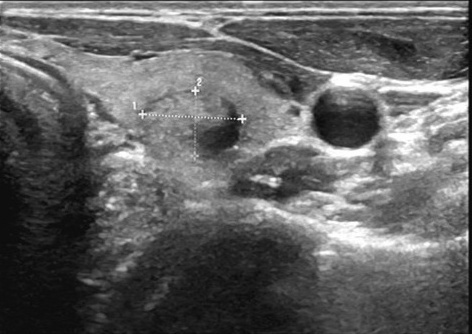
Still image from a thyroid ultrasound examination.
The image carries calipers.
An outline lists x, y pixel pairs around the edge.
Biopsy-proven benign nodule at [137, 113, 142, 125, 158, 140, 192, 150, 216, 150, 233, 144, 244, 133, 243, 114, 228, 95, 214, 91, 159, 92, 144, 102].